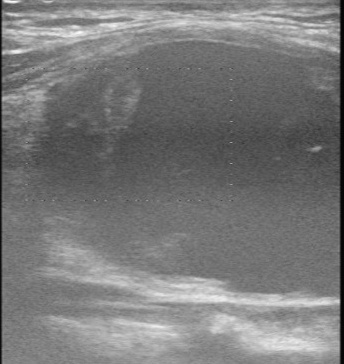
Still image from a thyroid ultrasound examination.
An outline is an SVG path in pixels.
Ultrasound: Thyroid nodule: M28 67L24 189L44 227L83 260L145 285L306 293L330 281L339 99L318 43L237 24L135 27L50 52Z.
Biopsy: benign.